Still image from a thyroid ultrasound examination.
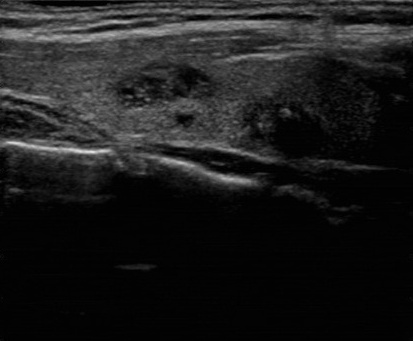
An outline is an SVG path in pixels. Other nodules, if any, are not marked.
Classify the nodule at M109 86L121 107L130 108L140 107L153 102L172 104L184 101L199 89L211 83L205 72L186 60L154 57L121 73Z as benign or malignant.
It was malignant on biopsy.